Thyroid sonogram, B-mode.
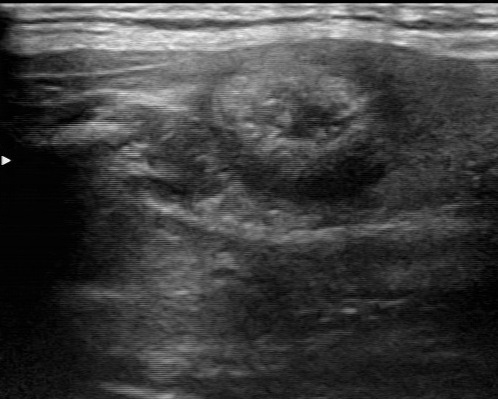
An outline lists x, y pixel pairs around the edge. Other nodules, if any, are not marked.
Location: [208, 100, 225, 151, 238, 169, 264, 189, 326, 198, 375, 184, 396, 163, 403, 103, 392, 87, 353, 63, 253, 55]
Cytology: malignant